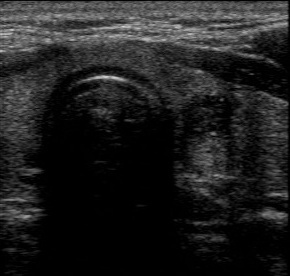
Grey-scale thyroid ultrasound image.
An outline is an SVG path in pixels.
Malignant nodule (needle biopsy): M184 94L177 108V137L189 149L218 152L233 157L238 152V124L234 96L214 87L198 88Z.